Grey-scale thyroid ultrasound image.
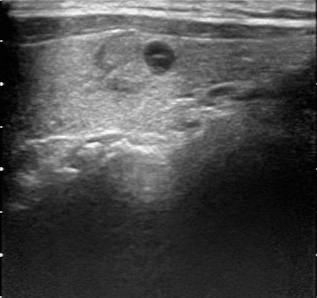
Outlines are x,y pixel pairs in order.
The nodule is at [179,51,171,43,157,37,143,35,133,28,109,33,90,47,89,75,94,83,105,92,121,96,139,96,177,70,181,60]. Needle biopsy: malignant.